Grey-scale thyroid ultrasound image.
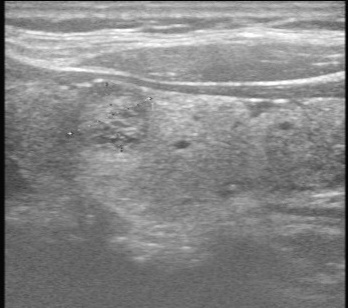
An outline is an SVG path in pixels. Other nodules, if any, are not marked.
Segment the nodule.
M87 91L77 111V126L89 144L99 146H127L140 136L144 130V102L138 91L119 86H95Z
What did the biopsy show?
It was benign on biopsy.